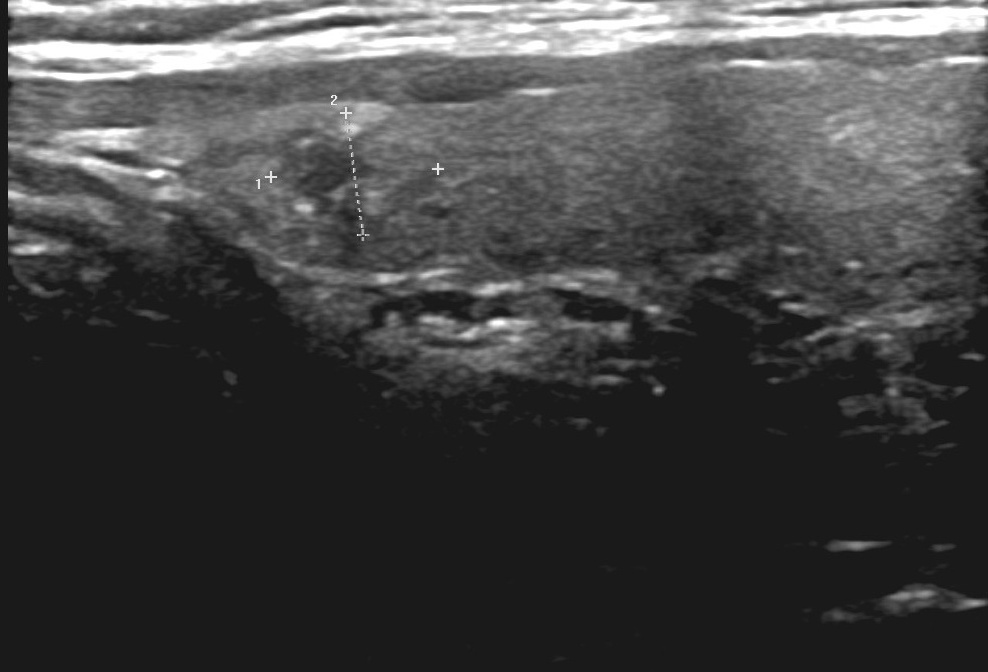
Grey-scale thyroid ultrasound image.
The image carries calipers.
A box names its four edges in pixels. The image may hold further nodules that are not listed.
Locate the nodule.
left=261, top=109, right=440, bottom=236
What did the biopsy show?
It was malignant on biopsy.